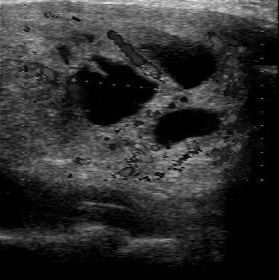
Still image from a thyroid ultrasound examination.
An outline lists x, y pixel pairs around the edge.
Location: [17, 42, 9, 59, 9, 99, 25, 145, 37, 160, 89, 181, 160, 190, 236, 178, 246, 161, 257, 80, 245, 45, 232, 35, 180, 19, 66, 11, 42, 18]
Cytology: benign